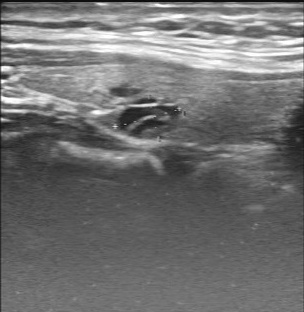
B-mode ultrasound of the thyroid.
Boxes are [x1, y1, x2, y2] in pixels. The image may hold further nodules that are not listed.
{"nodules": [{"box": [88, 83, 185, 141]}], "biopsy": "malignant"}